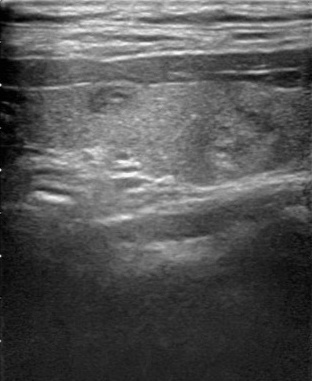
Neck ultrasound showing the thyroid, grey scale.
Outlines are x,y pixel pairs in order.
Biopsy-proven benign nodule at [84,93,84,100,87,109,94,113,104,114,131,113,142,108,145,99,143,90,138,87,128,85,117,85,111,83,94,84,90,86]. Its width is about a fifth of the image's.